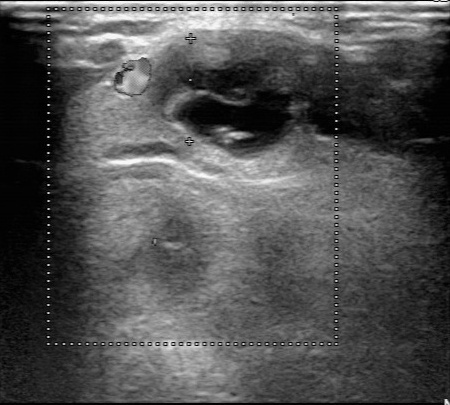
Still image from a thyroid ultrasound examination.
The image carries calipers.
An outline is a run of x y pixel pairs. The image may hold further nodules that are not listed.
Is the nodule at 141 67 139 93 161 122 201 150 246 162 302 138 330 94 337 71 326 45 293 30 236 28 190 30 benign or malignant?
Malignant.